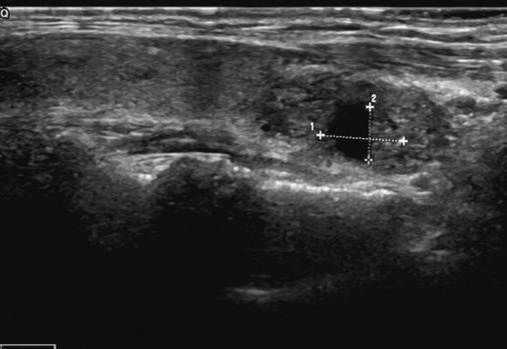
Grey-scale thyroid ultrasound image.
Calipers have been placed.
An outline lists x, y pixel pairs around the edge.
Findings: There is a thyroid nodule at [346, 92, 325, 134, 347, 161, 373, 175, 409, 177, 427, 171, 440, 160, 448, 145, 452, 127, 445, 106, 427, 91, 415, 86, 362, 79].
Cytology: benign.